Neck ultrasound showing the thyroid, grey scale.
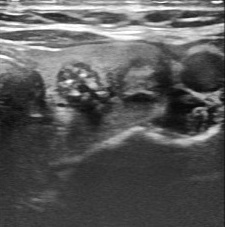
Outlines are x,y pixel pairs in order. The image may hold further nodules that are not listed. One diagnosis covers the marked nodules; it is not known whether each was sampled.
Location: [160,71,155,62,138,54,125,58,116,67,74,57,61,63,56,72,54,106,68,110,86,122,98,122,108,115,116,99,123,106,157,103,160,95] (lobed; may hold touching nodules)
Diagnosis: malignant (for the image as a whole)